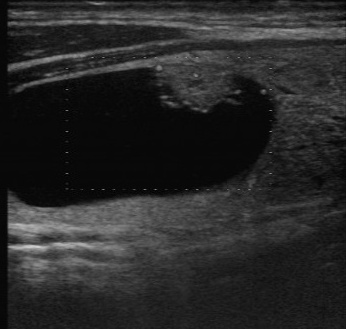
Still image from a thyroid ultrasound examination.
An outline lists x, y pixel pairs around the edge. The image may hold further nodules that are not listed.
Biopsy-proven benign nodule at [270, 91, 245, 75, 188, 64, 94, 72, 31, 85, 19, 94, 9, 124, 11, 191, 23, 203, 61, 205, 173, 196, 226, 184, 262, 155, 274, 116].